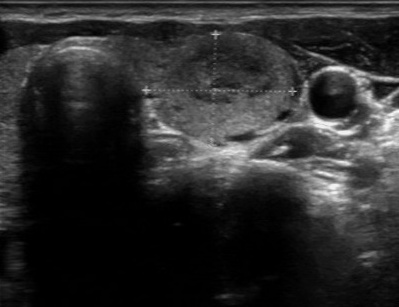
B-mode thyroid ultrasound.
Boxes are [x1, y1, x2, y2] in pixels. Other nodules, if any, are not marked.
{"nodules": [{"box": [147, 30, 303, 149]}], "biopsy": "benign"}